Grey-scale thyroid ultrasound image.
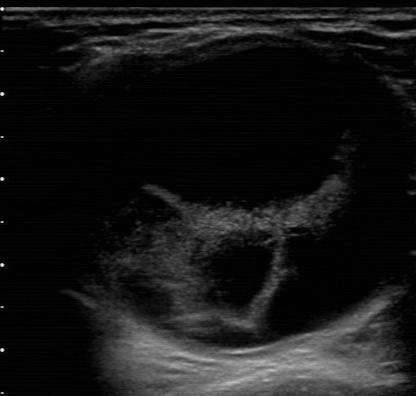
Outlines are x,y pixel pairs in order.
nodule: [329,41,234,35,121,55,79,75,6,151,17,224,84,286,197,343,243,350,338,325,386,290,403,256,416,136,389,82]
biopsy: benign